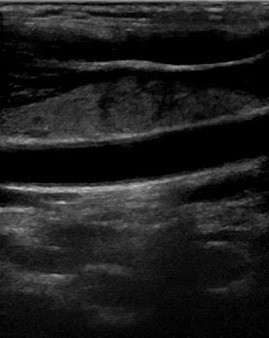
Thyroid sonogram, B-mode.
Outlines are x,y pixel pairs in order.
There is a thyroid nodule at [108,86,103,96,101,114,118,127,139,135,152,127,163,108,166,99,165,97,155,90,131,79,126,79]. Its width is about a quarter of the image's. Cytology from needle biopsy was benign.